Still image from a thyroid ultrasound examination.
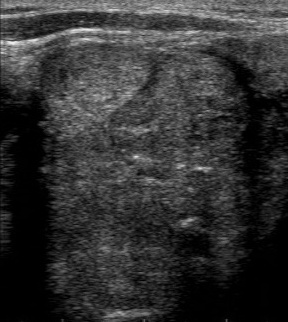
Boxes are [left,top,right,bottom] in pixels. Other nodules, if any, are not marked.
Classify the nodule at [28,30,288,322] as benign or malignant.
Benign.